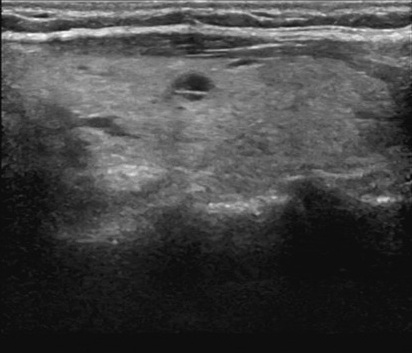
B-mode thyroid ultrasound.
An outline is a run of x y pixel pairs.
The nodule is at 212 79 199 74 181 75 171 80 171 91 175 99 190 101 200 100 210 94 212 89. It spans about a tenth of the image width. The diagnosis on record is benign.